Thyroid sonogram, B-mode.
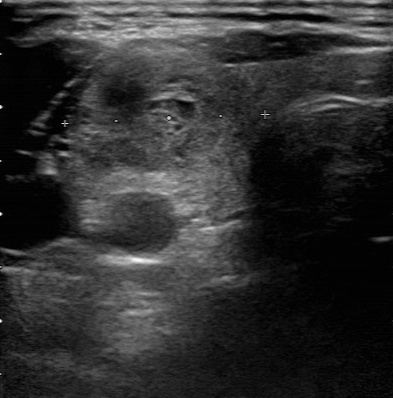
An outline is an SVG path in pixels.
Findings: A focal thyroid nodule is seen at M109 67L99 85L98 99L111 148L124 165L139 171H179L219 149L224 132L223 95L213 73L185 56L152 50L128 53Z.
Cytology: benign.